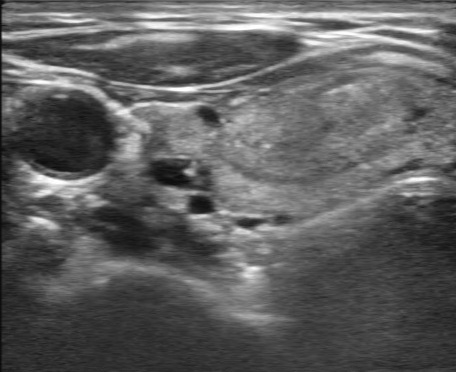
Grey-scale thyroid ultrasound image.
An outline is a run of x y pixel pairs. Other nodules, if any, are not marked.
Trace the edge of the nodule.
439 104 430 91 404 77 372 70 347 71 278 89 240 108 215 130 205 149 232 170 274 187 313 188 420 145 437 122
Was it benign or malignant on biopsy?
Benign.